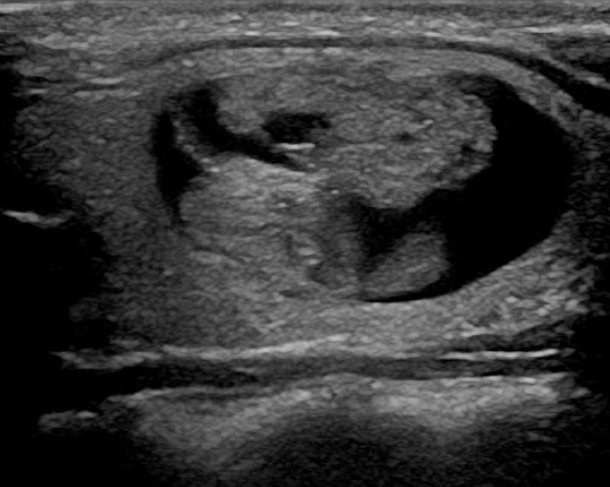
Thyroid sonogram, B-mode.
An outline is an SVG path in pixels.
A thyroid nodule, benign on biopsy, at M145 121L154 200L184 258L240 295L317 310L445 301L538 248L573 202L593 134L569 103L516 76L332 52L258 53L171 84Z.